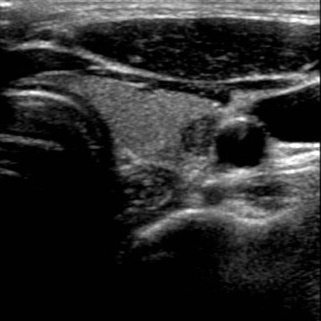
Thyroid sonogram, B-mode.
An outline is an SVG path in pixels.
Findings: Thyroid nodule: M223 112L208 111L198 113L191 120L182 124L178 132V143L182 152L189 156H197L206 159L214 156L217 151L218 130L224 117Z. Its width is about an eighth of the image's.
Cytology: benign.